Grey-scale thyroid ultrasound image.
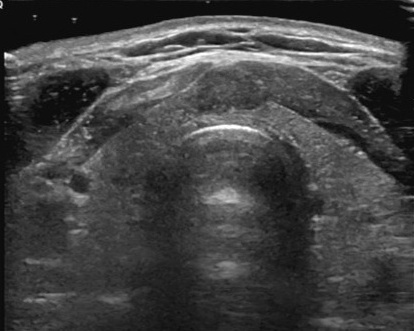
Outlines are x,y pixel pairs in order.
Findings: The nodule is at [266,79,251,71,228,65,208,73,198,82,194,91,193,102,200,115,213,116,222,113,248,112,266,102,269,96,269,86]. It spans about a fifth of the image width.
Cytology: malignant.